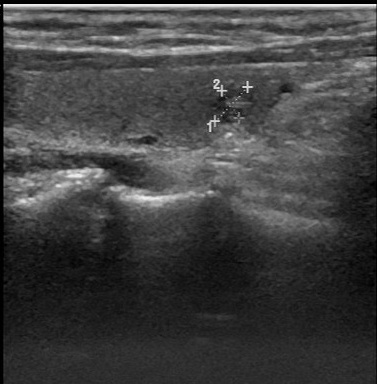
B-mode thyroid ultrasound.
Calipers are visible.
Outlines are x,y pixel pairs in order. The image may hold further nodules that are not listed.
Nodule: [219,88,213,95,211,101,212,120,222,124,235,124,243,122,248,119,253,111,255,103,253,93,247,88,238,84,227,84]
Recorded diagnosis: benign